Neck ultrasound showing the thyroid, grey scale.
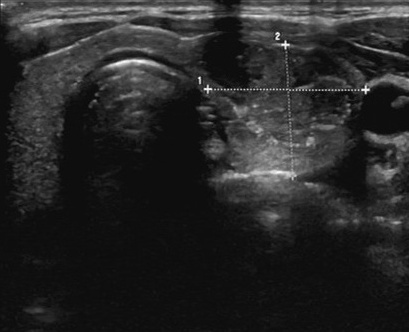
The image carries calipers.
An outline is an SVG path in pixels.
A focal thyroid nodule is seen at M190 49L189 61L206 73L234 118L274 162L291 164L297 154L332 141L362 108V92L353 74L316 43L289 42L249 32H209Z. Malignant on needle biopsy.